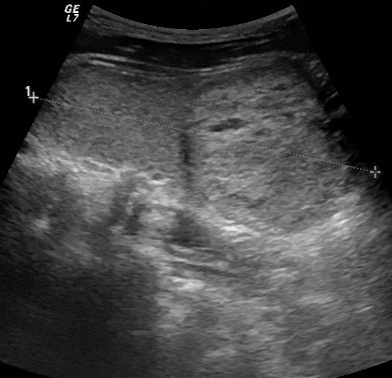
Grey-scale thyroid ultrasound image.
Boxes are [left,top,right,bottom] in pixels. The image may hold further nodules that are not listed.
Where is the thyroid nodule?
[179,68,378,240]
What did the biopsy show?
Cytology from needle biopsy was benign.